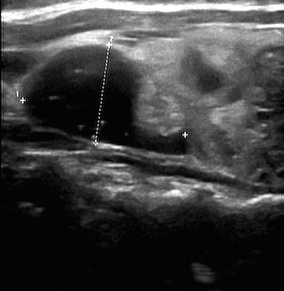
Grey-scale thyroid ultrasound image.
Calipers have been placed.
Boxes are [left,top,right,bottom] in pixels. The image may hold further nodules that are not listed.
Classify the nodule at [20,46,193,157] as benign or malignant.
Benign.